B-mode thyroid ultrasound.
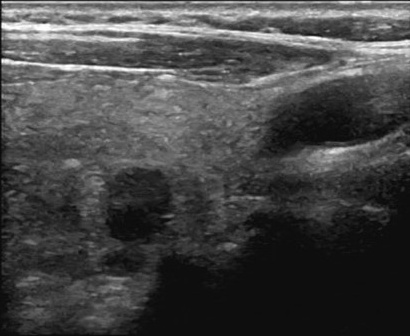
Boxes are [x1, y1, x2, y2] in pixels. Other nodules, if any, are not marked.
A thyroid nodule, benign on biopsy, at [105, 164, 178, 247]. It spans about a sixth of the image width.